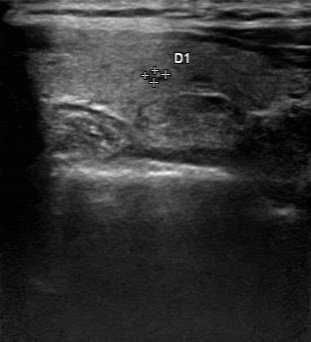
B-mode ultrasound of the thyroid.
The image carries calipers.
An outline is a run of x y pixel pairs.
Thyroid nodule: 142 74 156 83 161 83 167 80 168 71 156 66 146 66. The diagnosis on record is benign.